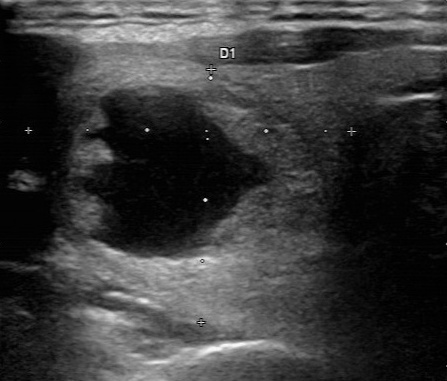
Still image from a thyroid ultrasound examination.
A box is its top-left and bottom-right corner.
The nodule is at (59, 80), (330, 263). Its width is about three fifths of the image's. It was benign on biopsy.